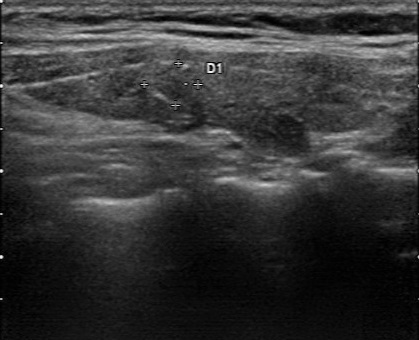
B-mode ultrasound of the thyroid.
Calipers are visible.
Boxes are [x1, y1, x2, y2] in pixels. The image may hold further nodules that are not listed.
A focal thyroid nodule is seen at [142, 60, 198, 105]. Its width is about an eighth of the image's. Benign on needle biopsy.